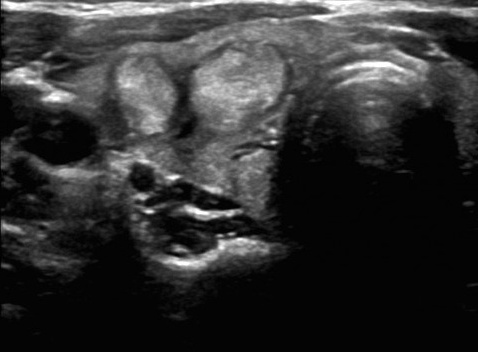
B-mode ultrasound of the thyroid.
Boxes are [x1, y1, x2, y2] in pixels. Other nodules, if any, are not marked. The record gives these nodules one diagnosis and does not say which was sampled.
Finding: There are two marked nodules (left to right): [111, 54, 176, 136]; [184, 36, 287, 133].
Diagnosis on record: malignant, recorded for the image as a whole.